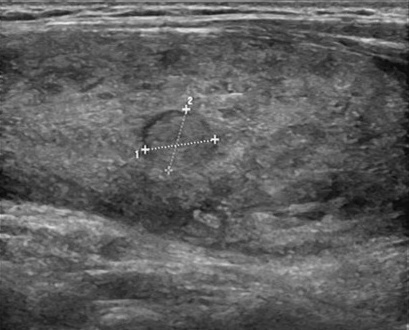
Neck ultrasound showing the thyroid, grey scale.
The image carries calipers.
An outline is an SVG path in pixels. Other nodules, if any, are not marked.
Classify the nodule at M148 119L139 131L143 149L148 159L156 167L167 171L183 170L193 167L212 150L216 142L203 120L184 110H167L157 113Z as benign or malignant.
Benign.